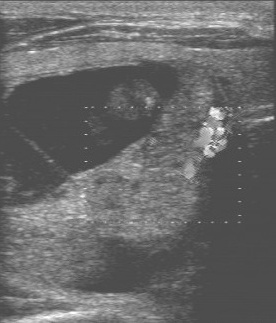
Thyroid ultrasound.
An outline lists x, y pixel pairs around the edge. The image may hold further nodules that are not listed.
A thyroid nodule, benign on biopsy, at [175, 67, 161, 62, 49, 74, 15, 85, 0, 99, 0, 173, 7, 186, 24, 193, 52, 187, 137, 142, 161, 119, 179, 88]. It spans about two thirds of the image width.